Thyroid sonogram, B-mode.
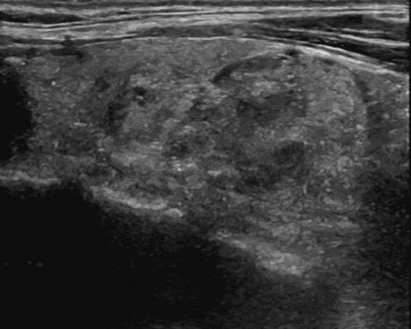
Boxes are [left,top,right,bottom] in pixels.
Finding: A focal thyroid nodule is seen at [91,50,385,214]. Its width is about three quarters of the image's.
Biopsy outcome: benign.